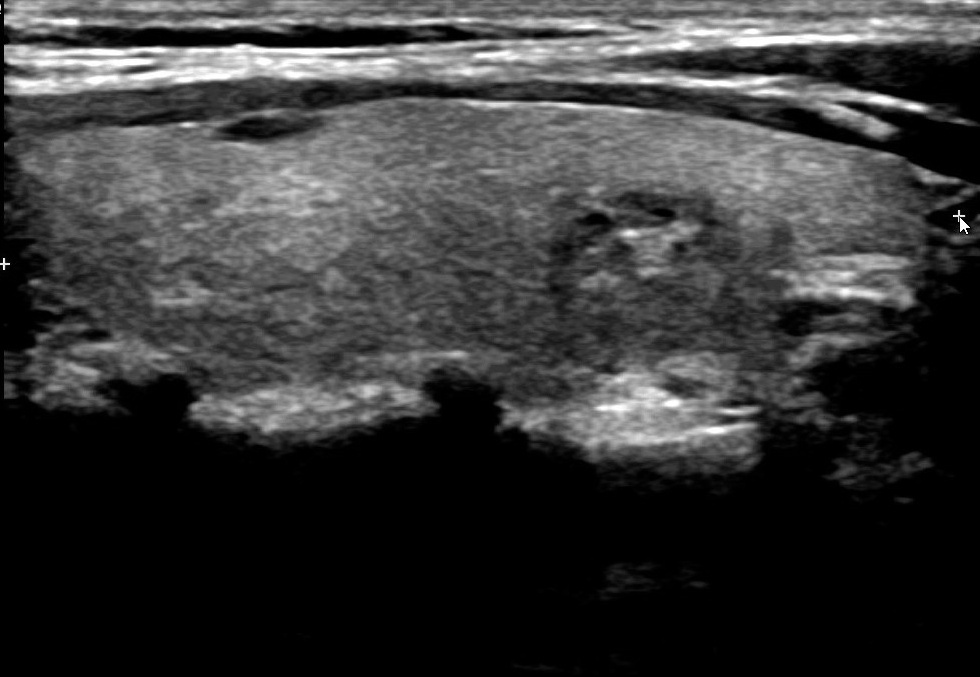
Still image from a thyroid ultrasound examination.
The image carries calipers.
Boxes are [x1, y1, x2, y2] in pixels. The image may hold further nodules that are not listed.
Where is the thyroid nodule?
[545, 179, 749, 380]
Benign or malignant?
Benign.